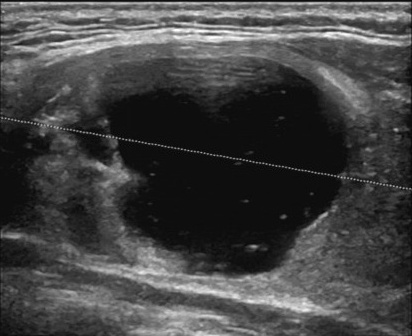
Thyroid sonogram, B-mode.
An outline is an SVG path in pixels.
nodule: M378 104L360 81L282 45L148 40L78 50L38 68L12 94L0 120V171L32 233L71 250L182 281L265 282L314 267L362 222L384 156Z
biopsy: benign